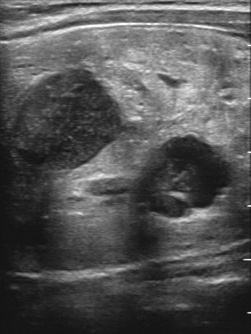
Grey-scale thyroid ultrasound image.
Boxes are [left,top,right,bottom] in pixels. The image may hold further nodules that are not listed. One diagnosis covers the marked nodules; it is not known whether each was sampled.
Findings: There are two marked nodules (left to right): [8,68,121,172]; [138,137,227,217].
Recorded diagnosis: benign, recorded for the image as a whole.